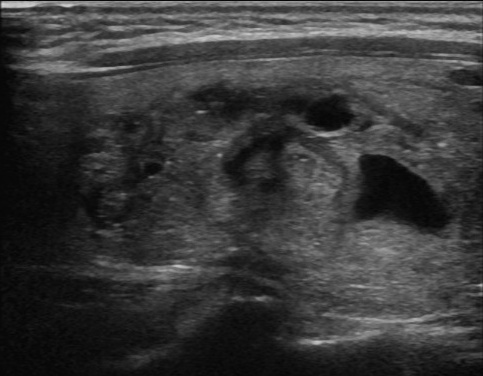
Thyroid sonogram, B-mode.
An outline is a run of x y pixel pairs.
Nodule: 75 149 88 239 99 256 131 265 208 266 299 284 350 223 383 218 456 238 483 224 483 129 396 113 343 81 196 85 187 95 155 96 140 112 97 117
Biopsy result: benign